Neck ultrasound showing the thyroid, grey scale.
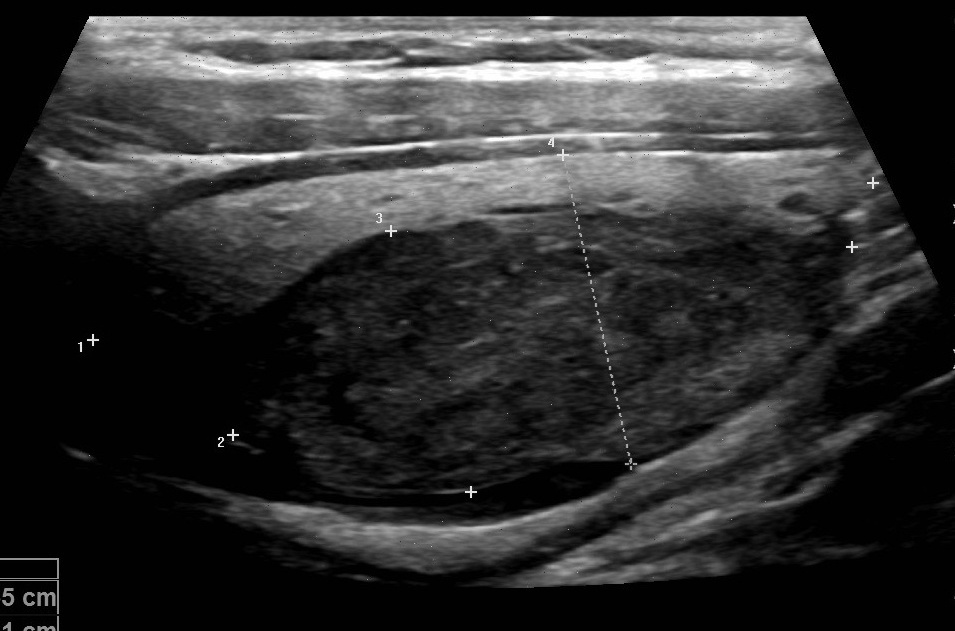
Calipers have been placed.
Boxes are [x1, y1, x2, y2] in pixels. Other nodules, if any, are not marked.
Thyroid nodule: [240, 200, 850, 497]. Needle biopsy: benign.